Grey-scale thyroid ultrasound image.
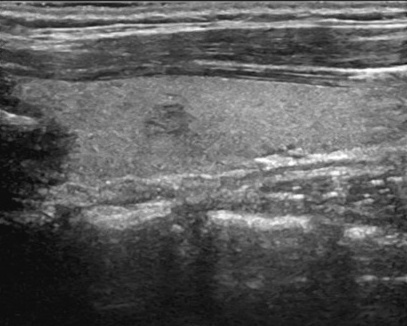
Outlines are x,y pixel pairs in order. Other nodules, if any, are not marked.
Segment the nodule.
[197,119,188,101,177,97,155,99,142,115,138,134,164,146,181,140,198,136]
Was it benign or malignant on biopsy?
Needle biopsy: malignant.